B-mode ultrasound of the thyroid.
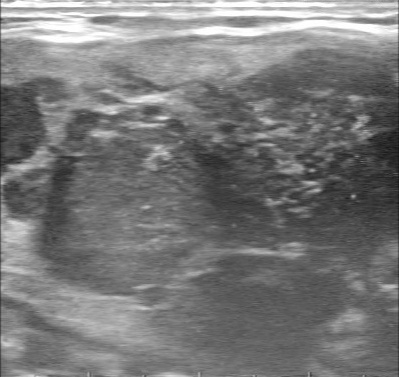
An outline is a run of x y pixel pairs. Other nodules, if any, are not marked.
There is a thyroid nodule at 395 62 344 36 248 75 225 66 169 82 130 58 107 59 76 83 59 139 4 177 0 216 26 226 28 259 47 284 128 308 159 308 186 267 212 255 290 257 353 283 399 241. Cytology from needle biopsy was malignant.